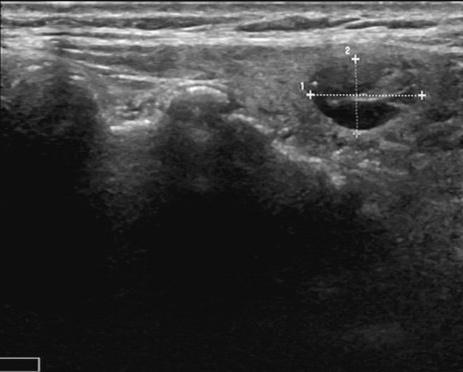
Grey-scale thyroid ultrasound image.
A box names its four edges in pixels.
nodule: left=306, top=53, right=423, bottom=133
biopsy: benign